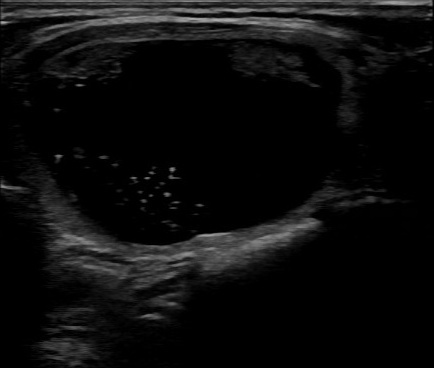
B-mode ultrasound of the thyroid.
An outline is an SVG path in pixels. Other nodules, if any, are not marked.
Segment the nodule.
M33 57L28 104L38 154L79 219L111 240L163 245L293 216L332 176L346 66L337 44L315 34L251 25L116 26L66 36Z
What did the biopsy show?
Benign.